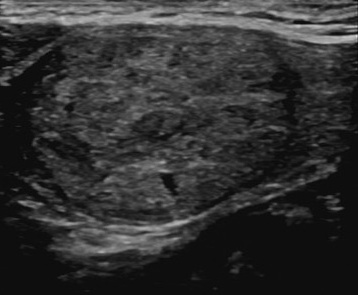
Grey-scale thyroid ultrasound image.
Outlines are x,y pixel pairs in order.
Nodule: [6,78,1,160,8,185,92,232,149,234,285,195,317,171,323,114,315,80,288,40,260,27,107,22,59,35]
Biopsy result: benign